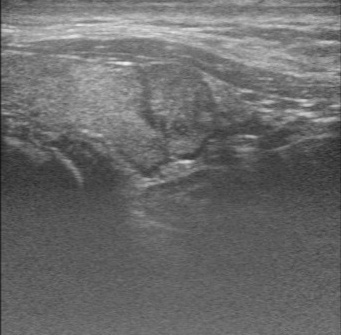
Still image from a thyroid ultrasound examination.
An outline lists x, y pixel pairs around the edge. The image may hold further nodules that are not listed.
{"nodules": [{"outline": [145, 56, 131, 65, 139, 86, 132, 96, 132, 109, 140, 122, 126, 122, 116, 132, 109, 151, 141, 178, 166, 180, 175, 162, 197, 159, 204, 144, 224, 126, 205, 72, 184, 60]}], "biopsy": "malignant"}